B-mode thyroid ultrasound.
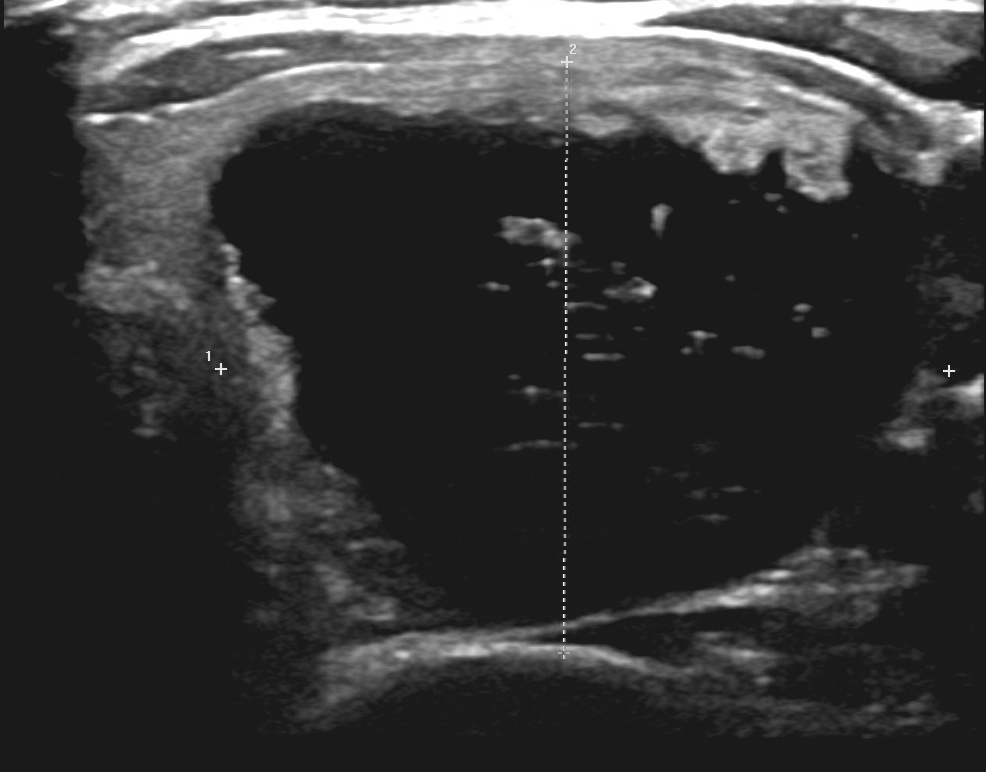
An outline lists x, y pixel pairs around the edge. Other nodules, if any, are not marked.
{"nodules": [{"outline": [843, 120, 712, 66, 566, 65, 285, 98, 234, 121, 205, 155, 198, 228, 228, 417, 272, 537, 345, 600, 446, 637, 784, 583, 861, 537, 903, 492, 954, 364, 922, 217]}], "biopsy": "benign"}